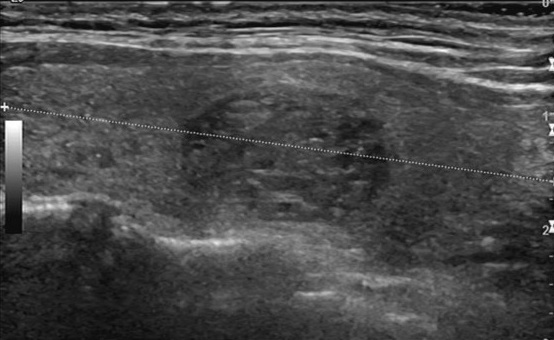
Grey-scale thyroid ultrasound image.
The image carries calipers.
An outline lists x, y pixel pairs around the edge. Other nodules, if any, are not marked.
The nodule is at [383, 128, 371, 107, 342, 93, 301, 89, 226, 94, 184, 118, 179, 132, 182, 170, 192, 189, 248, 219, 271, 224, 320, 222, 362, 211, 378, 199, 390, 167]. Biopsy result: benign.